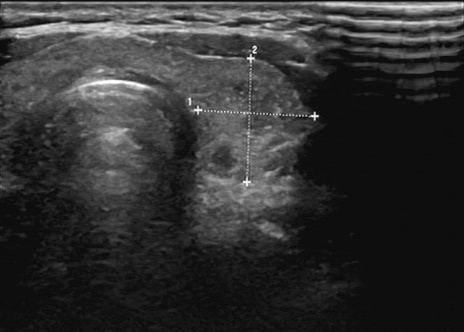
Grey-scale thyroid ultrasound image.
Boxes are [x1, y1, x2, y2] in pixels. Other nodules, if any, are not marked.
{"nodules": [{"box": [193, 55, 314, 181]}], "biopsy": "malignant"}